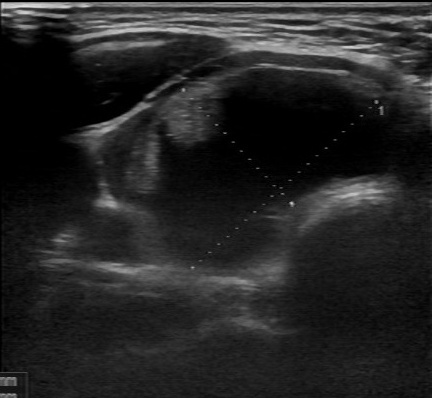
Still image from a thyroid ultrasound examination.
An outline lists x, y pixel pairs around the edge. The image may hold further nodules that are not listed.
{"nodules": [{"outline": [387, 98, 349, 71, 275, 61, 188, 79, 160, 99, 132, 134, 121, 174, 128, 217, 151, 254, 173, 268, 218, 275, 273, 254, 308, 199, 389, 164, 398, 129]}], "biopsy": "benign"}